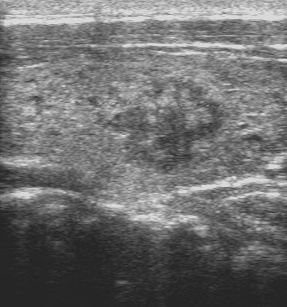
Neck ultrasound showing the thyroid, grey scale.
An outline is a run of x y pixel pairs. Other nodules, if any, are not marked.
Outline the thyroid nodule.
92 91 88 98 94 120 126 152 122 160 146 176 171 176 191 168 198 160 196 147 215 140 226 121 226 109 215 87 165 69 149 67
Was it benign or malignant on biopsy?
Biopsy result: malignant.